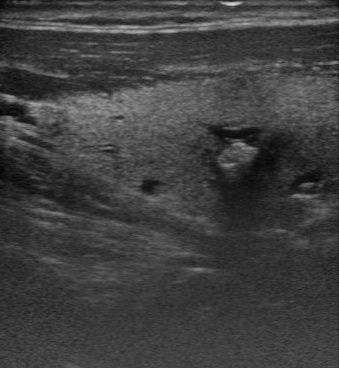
Neck ultrasound showing the thyroid, grey scale.
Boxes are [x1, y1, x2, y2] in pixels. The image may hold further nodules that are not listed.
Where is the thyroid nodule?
[214, 137, 264, 175]
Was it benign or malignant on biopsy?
Malignant.